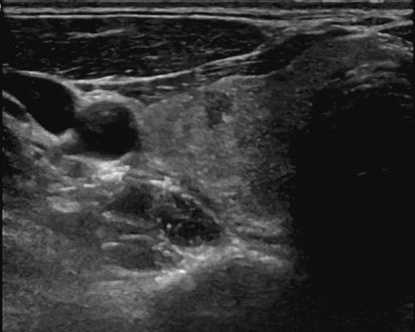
Grey-scale thyroid ultrasound image.
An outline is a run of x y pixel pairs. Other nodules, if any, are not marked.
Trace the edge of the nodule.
184 94 184 104 205 111 207 113 212 125 220 129 228 123 234 104 231 92 208 84
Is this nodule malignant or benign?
It is recorded as malignant.